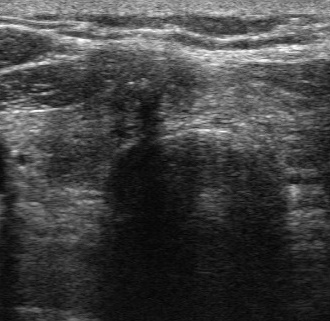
Neck ultrasound showing the thyroid, grey scale.
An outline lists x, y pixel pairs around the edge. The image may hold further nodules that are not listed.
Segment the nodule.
[212, 74, 180, 52, 130, 40, 88, 50, 81, 100, 45, 113, 28, 138, 31, 146, 44, 153, 37, 168, 45, 189, 108, 191, 120, 160, 132, 150, 162, 142, 169, 118, 189, 120, 197, 99, 209, 92]
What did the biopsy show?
Malignant.